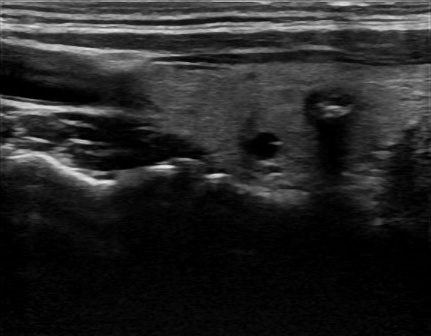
B-mode ultrasound of the thyroid.
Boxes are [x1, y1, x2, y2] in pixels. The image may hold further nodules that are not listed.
{"nodules": [{"box": [298, 89, 359, 122]}], "recorded_diagnosis": "malignant"}